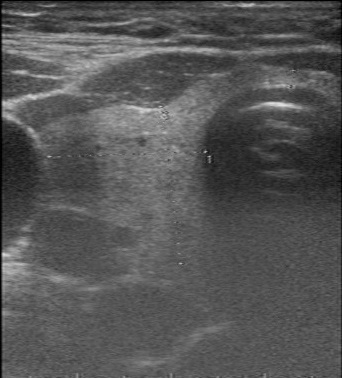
B-mode ultrasound of the thyroid.
The image carries calipers.
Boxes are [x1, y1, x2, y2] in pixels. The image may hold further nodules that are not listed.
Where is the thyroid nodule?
[43, 132, 104, 201]
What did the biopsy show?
Needle biopsy: malignant.